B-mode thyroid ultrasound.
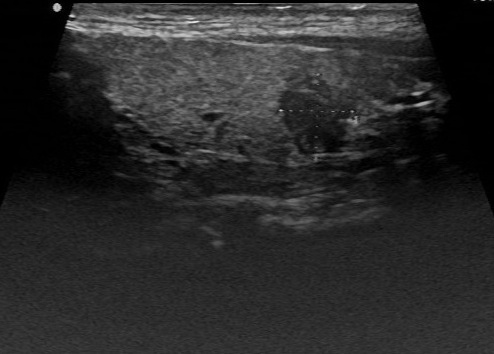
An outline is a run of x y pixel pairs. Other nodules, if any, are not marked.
A focal thyroid nodule is seen at 292 81 285 88 281 99 283 121 288 134 306 154 313 156 338 154 352 140 359 122 360 98 354 85 340 78 320 74. It was malignant on biopsy.